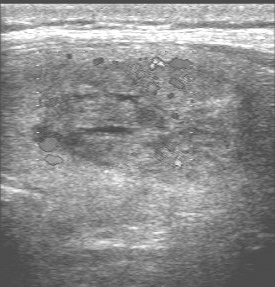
Thyroid ultrasound.
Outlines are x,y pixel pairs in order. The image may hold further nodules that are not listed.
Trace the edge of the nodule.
[32,118,30,128,34,137,71,163,106,172,140,171,162,158,174,136,167,114,159,108,115,94,78,93,52,100]
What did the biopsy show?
Benign.